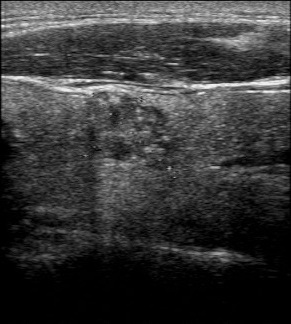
B-mode ultrasound of the thyroid.
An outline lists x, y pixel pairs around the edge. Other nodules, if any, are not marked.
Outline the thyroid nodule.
[86, 94, 81, 117, 81, 135, 85, 156, 89, 161, 117, 164, 139, 172, 160, 173, 180, 154, 183, 140, 178, 124, 172, 114, 160, 104, 120, 88, 98, 88]
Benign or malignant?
Cytology from needle biopsy was malignant.